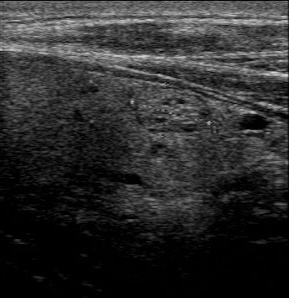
Thyroid sonogram, B-mode.
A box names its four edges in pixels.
Biopsy-proven malignant nodule at left=126, top=81, right=213, bottom=138.